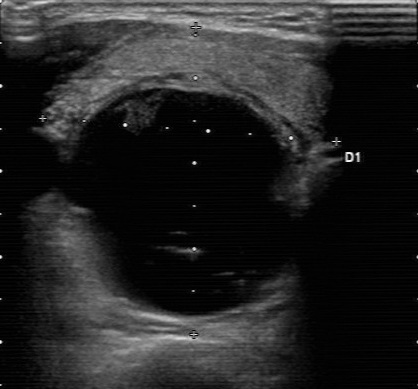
Neck ultrasound showing the thyroid, grey scale.
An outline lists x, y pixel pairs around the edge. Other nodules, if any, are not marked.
{"nodules": [{"outline": [92, 100, 62, 141, 58, 222, 84, 283, 132, 317, 178, 328, 243, 325, 291, 308, 303, 289, 310, 195, 307, 141, 297, 126, 237, 80, 189, 70, 126, 81]}], "biopsy": "benign"}